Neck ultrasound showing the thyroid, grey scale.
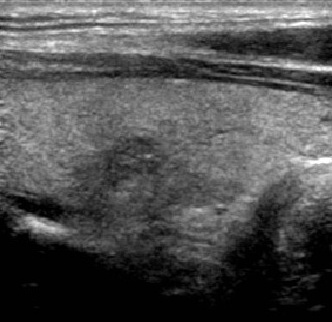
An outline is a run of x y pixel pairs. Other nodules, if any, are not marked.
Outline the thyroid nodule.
60 164 60 174 70 192 91 206 167 213 229 209 246 191 242 180 189 163 128 127 115 128 75 148
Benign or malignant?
Benign.